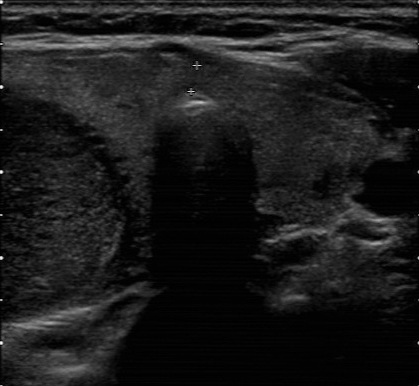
B-mode thyroid ultrasound.
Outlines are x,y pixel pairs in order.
A nodule is marked at [1,100,4,310,23,318,61,308,98,290,119,261,127,217,118,172,103,139,72,116,40,105]. It spans about a third of the image width. Benign on needle biopsy.